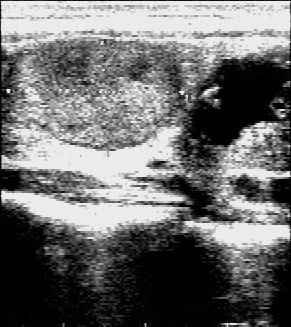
Neck ultrasound showing the thyroid, grey scale.
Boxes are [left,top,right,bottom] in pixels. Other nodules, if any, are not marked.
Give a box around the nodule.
[6,37,183,150]
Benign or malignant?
Biopsy result: benign.